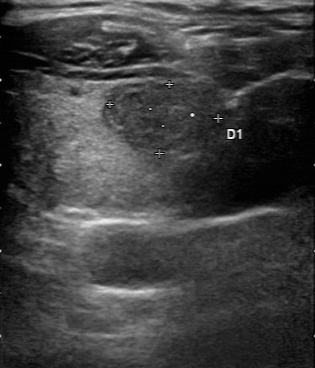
B-mode thyroid ultrasound.
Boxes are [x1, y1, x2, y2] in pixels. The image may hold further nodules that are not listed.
{"nodules": [{"box": [101, 73, 222, 161]}], "biopsy": "benign"}